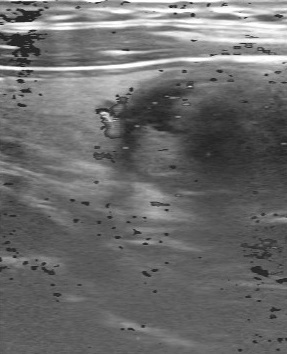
Thyroid ultrasound.
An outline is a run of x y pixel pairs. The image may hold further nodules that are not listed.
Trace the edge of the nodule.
99 101 93 150 104 172 191 215 222 223 270 224 287 217 287 69 232 59 173 62 112 87
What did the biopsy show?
Benign.